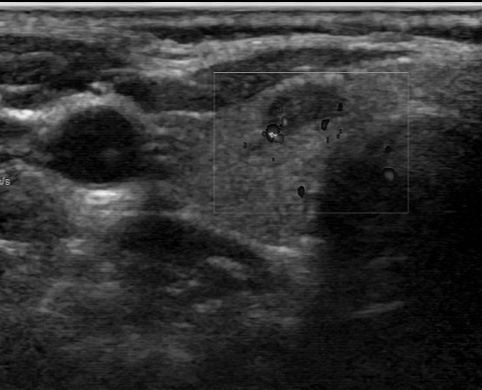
Still image from a thyroid ultrasound examination.
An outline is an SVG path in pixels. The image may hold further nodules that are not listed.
There is a thyroid nodule at M261 98L260 130L278 137L306 133H354L370 126L373 121L372 109L362 96L348 88L312 80L298 81L287 86L273 87Z. Its width is about a quarter of the image's. Biopsy result: benign.